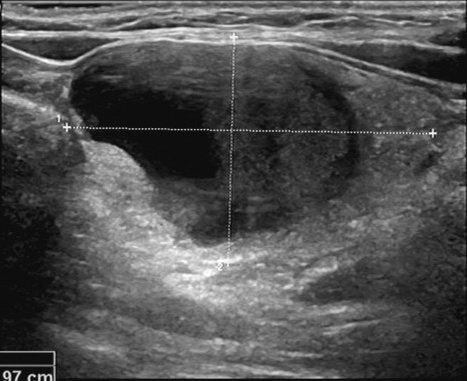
Grey-scale thyroid ultrasound image.
The image carries calipers.
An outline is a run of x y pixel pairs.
A thyroid nodule, benign on biopsy, at 64 86 65 125 90 170 165 237 222 263 258 260 366 212 429 170 448 135 448 115 431 95 269 43 157 38 109 47 70 67.